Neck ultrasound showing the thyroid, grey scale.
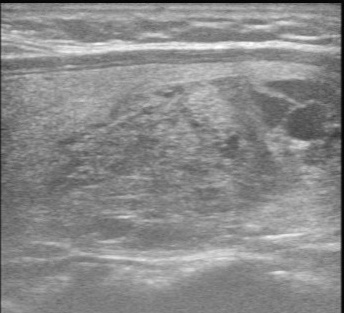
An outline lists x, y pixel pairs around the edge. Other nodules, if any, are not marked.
{"nodules": [{"outline": [328, 97, 310, 81, 289, 76, 151, 86, 91, 118, 58, 144, 45, 177, 46, 197, 69, 228, 99, 243, 157, 251, 201, 248, 328, 172, 334, 148]}], "biopsy": "benign"}